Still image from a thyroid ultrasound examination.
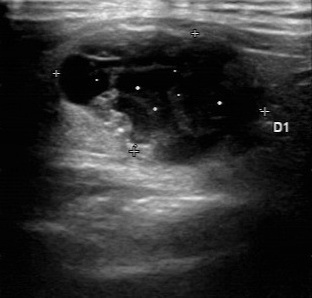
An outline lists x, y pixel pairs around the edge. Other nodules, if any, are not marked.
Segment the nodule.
[59, 57, 56, 90, 93, 111, 115, 147, 159, 162, 226, 164, 244, 154, 267, 117, 266, 82, 259, 66, 195, 32, 104, 34, 66, 47]
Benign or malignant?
Benign.